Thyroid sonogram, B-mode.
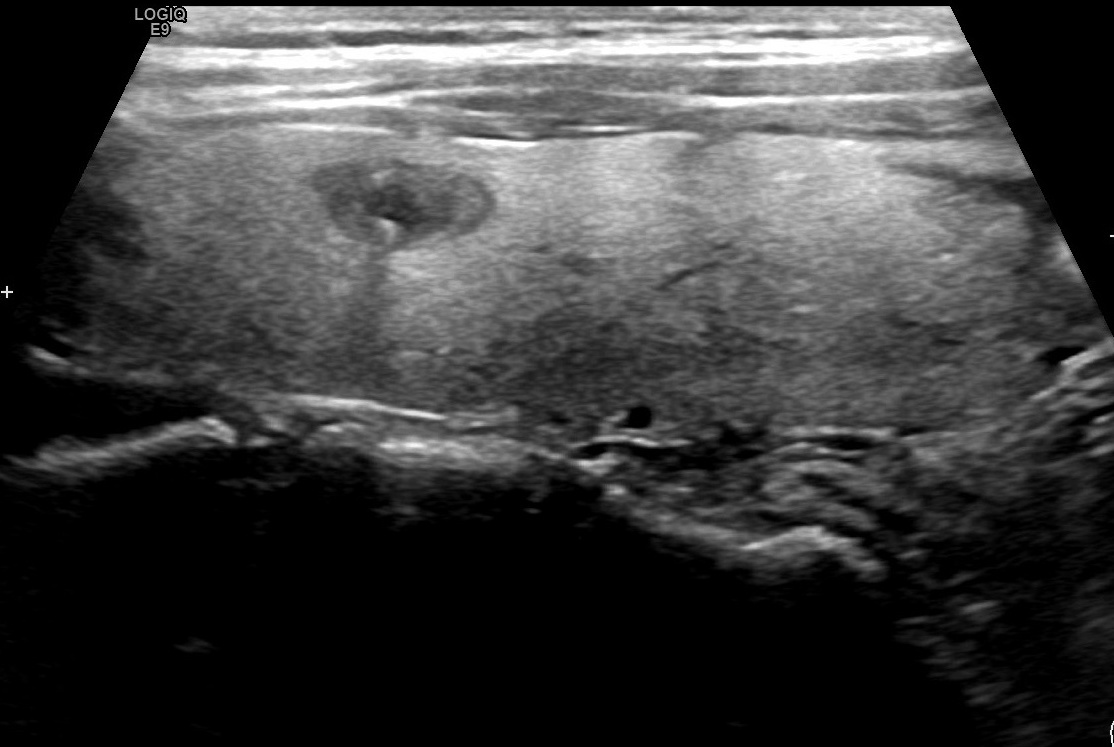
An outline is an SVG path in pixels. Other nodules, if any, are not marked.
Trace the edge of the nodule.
M307 181L346 238L366 253L444 248L484 231L502 206L494 184L444 164L410 160L394 152L330 157L312 166Z
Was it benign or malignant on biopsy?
Benign.